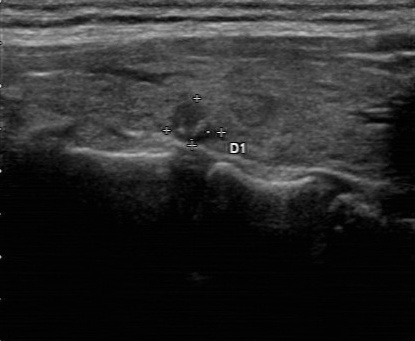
Still image from a thyroid ultrasound examination.
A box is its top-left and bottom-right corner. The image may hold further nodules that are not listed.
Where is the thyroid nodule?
(166, 98), (220, 147)
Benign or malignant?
Malignant on needle biopsy.